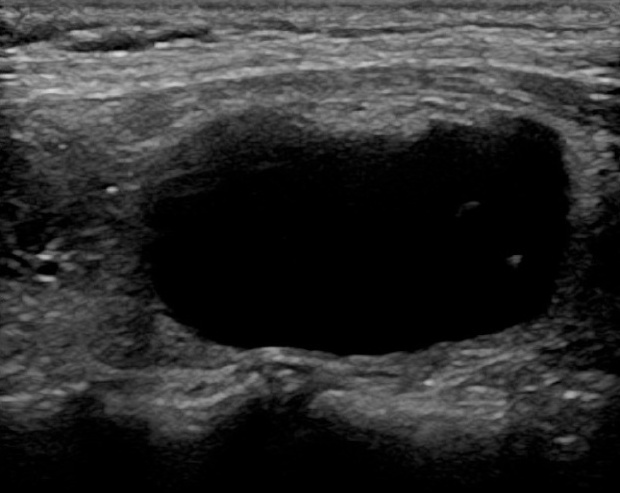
Still image from a thyroid ultrasound examination.
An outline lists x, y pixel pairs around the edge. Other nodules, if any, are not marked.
The nodule is at [112, 190, 120, 257, 167, 332, 208, 348, 334, 361, 530, 335, 562, 300, 578, 227, 565, 134, 518, 106, 447, 93, 300, 91, 235, 103, 154, 140].